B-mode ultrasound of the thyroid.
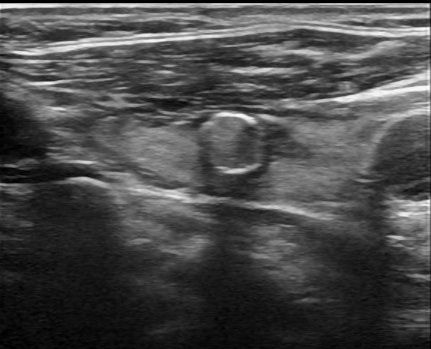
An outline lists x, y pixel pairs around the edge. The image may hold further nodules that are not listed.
{"nodules": [{"outline": [199, 133, 199, 148, 202, 159, 211, 168, 223, 173, 246, 173, 258, 169, 270, 160, 288, 156, 294, 150, 294, 138, 289, 129, 279, 122, 268, 122, 249, 113, 218, 112, 206, 120]}], "biopsy": "benign"}